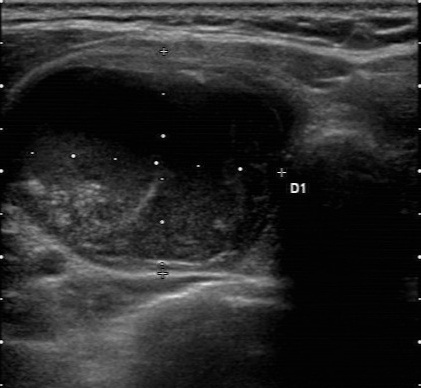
B-mode ultrasound of the thyroid.
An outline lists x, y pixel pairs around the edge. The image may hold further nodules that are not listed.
{"nodules": [{"outline": [2, 111, 0, 188, 8, 208, 71, 254, 124, 270, 223, 271, 259, 262, 306, 123, 296, 98, 265, 78, 113, 58, 56, 65, 28, 80]}], "biopsy": "benign"}